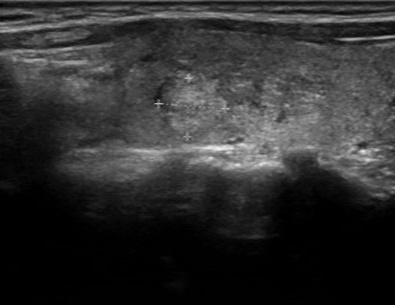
B-mode ultrasound of the thyroid.
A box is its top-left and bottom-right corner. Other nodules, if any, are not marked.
Location: (154, 71), (228, 143)
Cytology: benign